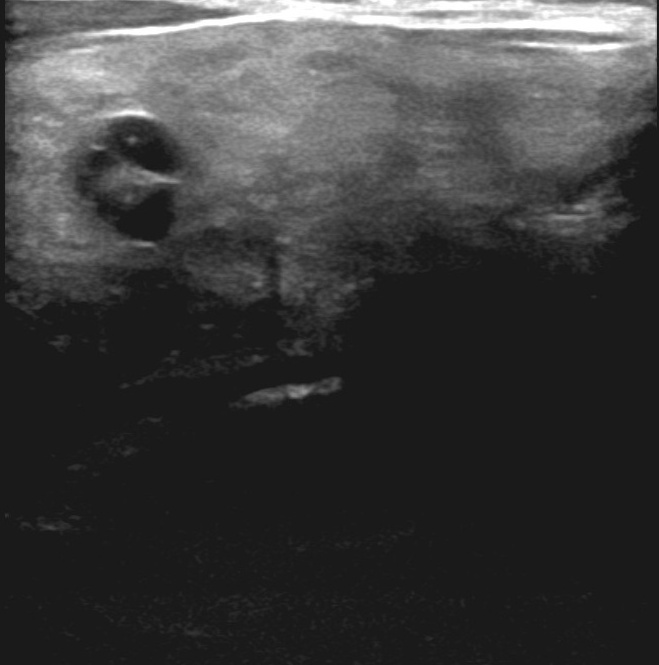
B-mode ultrasound of the thyroid.
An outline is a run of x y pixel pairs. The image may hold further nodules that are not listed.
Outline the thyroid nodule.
94 118 73 143 64 175 75 211 98 239 136 247 170 243 191 215 185 148 159 122 124 111
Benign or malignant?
Benign.